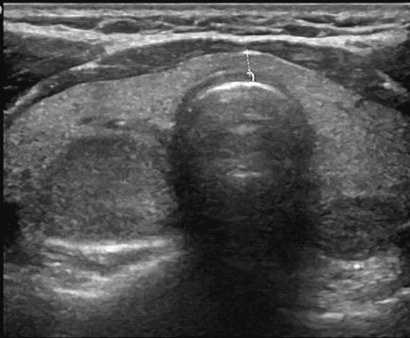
Neck ultrasound showing the thyroid, grey scale.
Calipers are visible.
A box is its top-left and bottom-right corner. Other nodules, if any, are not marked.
Finding: The nodule is at (4, 114), (189, 294).
Biopsy outcome: benign.